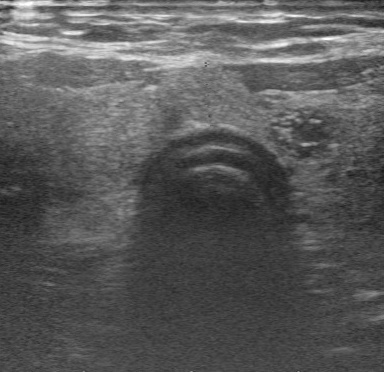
Neck ultrasound showing the thyroid, grey scale.
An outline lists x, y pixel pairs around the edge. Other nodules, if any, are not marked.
The nodule is at [334, 105, 325, 101, 316, 103, 288, 102, 274, 109, 268, 120, 267, 132, 269, 139, 280, 153, 292, 160, 309, 162, 327, 160, 339, 141, 339, 117]. Cytology from needle biopsy was malignant.